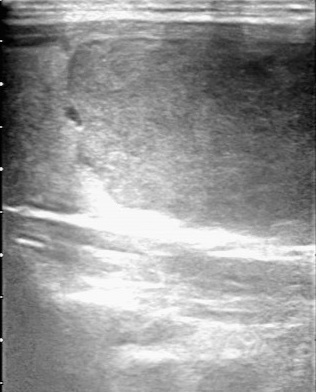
Neck ultrasound showing the thyroid, grey scale.
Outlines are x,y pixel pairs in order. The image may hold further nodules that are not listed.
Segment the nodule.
[72,47,60,84,67,154,110,202,281,247,316,244,315,42,126,34,87,38]
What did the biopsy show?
Benign.